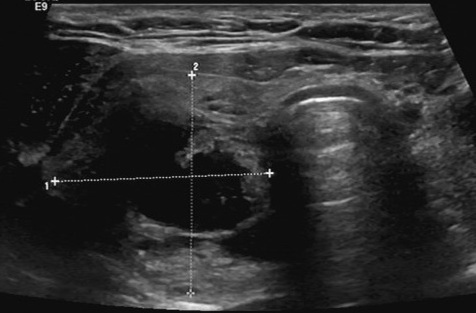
Thyroid sonogram, B-mode.
Calipers have been placed.
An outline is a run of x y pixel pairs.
Findings: There is a thyroid nodule at 66 139 67 167 80 199 120 231 192 240 239 231 266 216 269 196 257 148 238 129 200 106 153 99 110 104 81 118. Its width is about two fifths of the image's.
Cytology: benign.